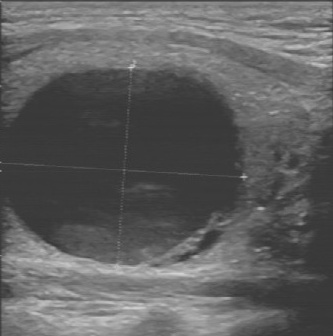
B-mode ultrasound of the thyroid.
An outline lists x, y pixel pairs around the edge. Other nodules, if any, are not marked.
{"nodules": [{"outline": [307, 101, 262, 66, 180, 56, 79, 64, 47, 78, 10, 110, 0, 133, 0, 193, 32, 241, 68, 259, 141, 272, 192, 265, 230, 241, 295, 184, 316, 144]}], "biopsy": "benign"}